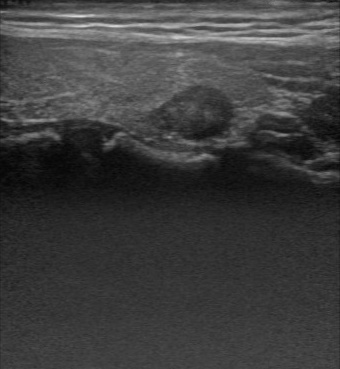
Thyroid sonogram, B-mode.
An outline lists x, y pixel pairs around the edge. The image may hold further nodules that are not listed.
{"nodules": [{"outline": [230, 94, 206, 80, 196, 81, 179, 88, 170, 98, 153, 104, 146, 111, 147, 120, 160, 141, 179, 145, 196, 142, 208, 145, 215, 144, 227, 139, 234, 127, 236, 108]}], "biopsy": "malignant"}